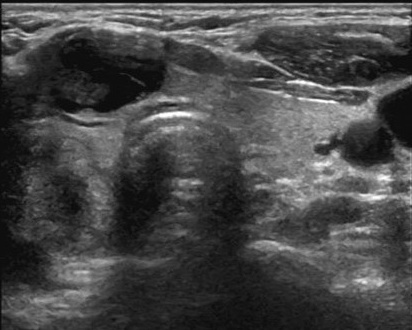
Thyroid sonogram, B-mode.
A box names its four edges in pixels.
Nodule: left=45, top=40, right=163, bottom=130
Biopsy result: benign